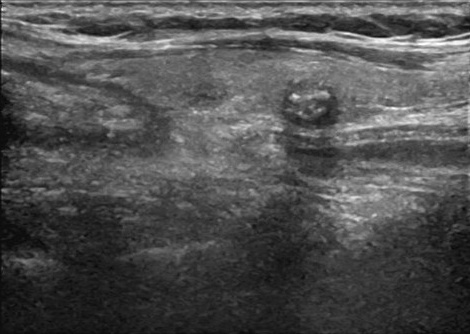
B-mode ultrasound of the thyroid.
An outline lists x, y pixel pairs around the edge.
A focal thyroid nodule is seen at [281, 88, 277, 99, 276, 113, 286, 122, 308, 132, 321, 132, 340, 120, 342, 109, 335, 89, 326, 83, 314, 78, 298, 76, 290, 78]. Biopsy result: malignant.